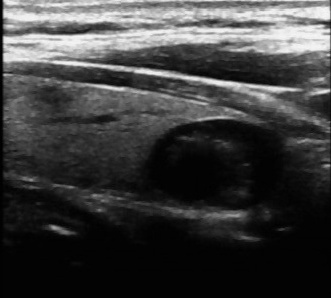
B-mode thyroid ultrasound.
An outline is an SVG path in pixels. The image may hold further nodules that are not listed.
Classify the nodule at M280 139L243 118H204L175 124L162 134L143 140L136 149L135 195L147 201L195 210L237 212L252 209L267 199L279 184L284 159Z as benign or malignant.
Benign on needle biopsy.